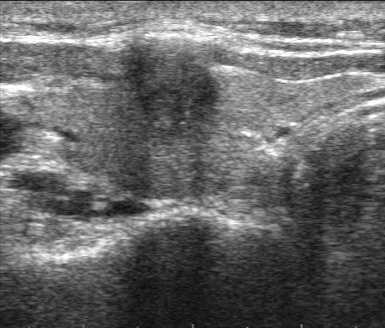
Still image from a thyroid ultrasound examination.
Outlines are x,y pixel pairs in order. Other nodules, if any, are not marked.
A nodule is marked at [128,44,125,48,124,65,148,114,161,124,179,129,210,129,220,109,220,84,213,73,188,53,141,42]. It spans about a quarter of the image width. Biopsy result: malignant.